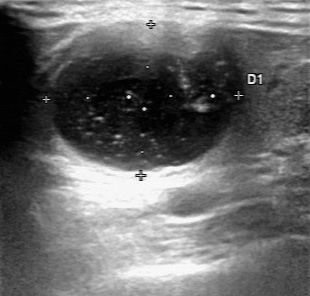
Still image from a thyroid ultrasound examination.
The image carries calipers.
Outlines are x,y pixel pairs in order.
Biopsy-proven benign nodule at [58,50,48,77,50,121,70,151,94,166,129,173,166,170,195,160,233,126,242,96,242,63,212,34,183,23,122,19,87,29].